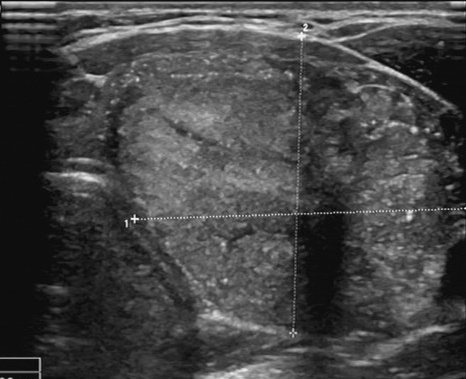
Neck ultrasound showing the thyroid, grey scale.
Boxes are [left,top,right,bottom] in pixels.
Findings: The nodule is at [96,57,466,337].
Cytology: malignant.